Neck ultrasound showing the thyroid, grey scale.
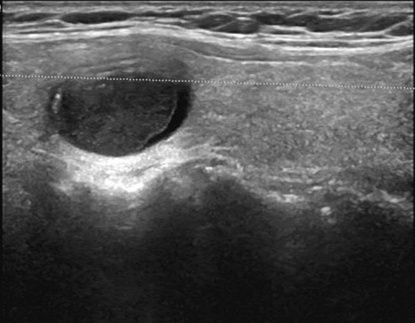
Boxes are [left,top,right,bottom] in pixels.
A thyroid nodule, benign on biopsy, at [44,55,191,156].